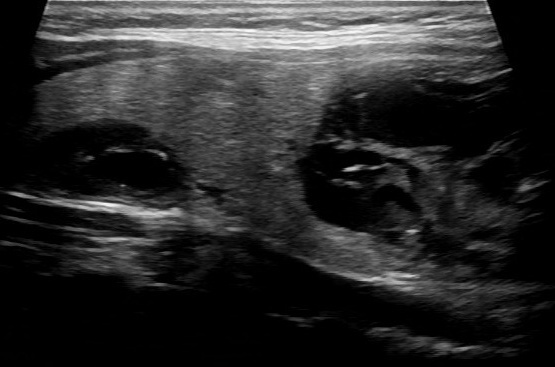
Still image from a thyroid ultrasound examination.
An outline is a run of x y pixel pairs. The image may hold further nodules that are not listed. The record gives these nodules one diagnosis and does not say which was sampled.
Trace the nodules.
Two nodules are marked, from left to right: 31 125 27 135 27 190 166 211 184 201 197 169 183 156 170 135 154 132 133 121 102 118 58 126; 507 55 388 58 343 74 321 107 305 156 295 162 310 214 375 243 385 272 453 284 555 282 555 199.
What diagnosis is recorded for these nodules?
The diagnosis recorded for this image is benign.